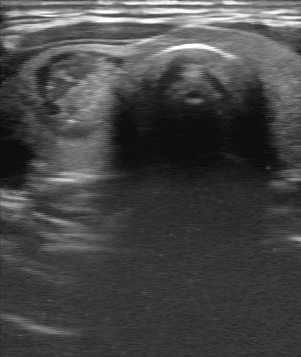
B-mode thyroid ultrasound.
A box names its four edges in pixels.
nodule: left=33, top=47, right=125, bottom=142
biopsy: benign